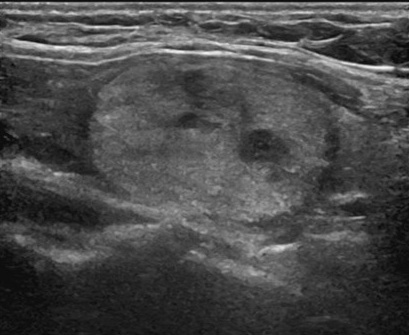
Thyroid sonogram, B-mode.
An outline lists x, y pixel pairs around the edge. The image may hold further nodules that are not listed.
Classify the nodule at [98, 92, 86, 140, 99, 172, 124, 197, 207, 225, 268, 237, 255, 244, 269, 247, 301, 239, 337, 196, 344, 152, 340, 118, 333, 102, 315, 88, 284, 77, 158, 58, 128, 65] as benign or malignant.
It was benign on biopsy.